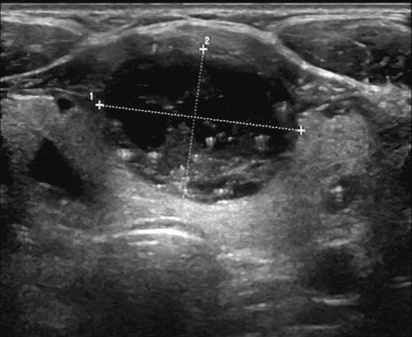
Thyroid sonogram, B-mode.
Calipers are visible.
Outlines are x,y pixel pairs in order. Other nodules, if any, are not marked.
Ultrasound: A nodule is marked at [106,68,97,97,104,135,122,163,158,189,209,203,242,201,271,185,297,149,302,121,280,75,247,49,199,39,158,39,125,51]. It spans about half of the image width.
Biopsy: benign.